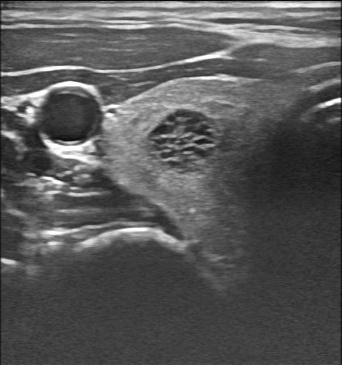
Grey-scale thyroid ultrasound image.
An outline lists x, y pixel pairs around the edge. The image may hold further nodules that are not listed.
{"nodules": [{"outline": [178, 107, 163, 116, 138, 143, 149, 163, 159, 170, 178, 175, 198, 175, 209, 170, 215, 163, 224, 139, 230, 130, 220, 120, 202, 110]}], "biopsy": "malignant"}